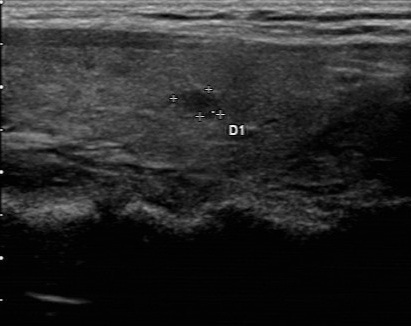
B-mode thyroid ultrasound.
Calipers are visible.
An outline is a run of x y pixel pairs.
A thyroid nodule, benign on biopsy, at 166 98 182 119 205 122 212 122 221 117 226 101 219 95 217 90 208 87 184 87 176 89 170 92.